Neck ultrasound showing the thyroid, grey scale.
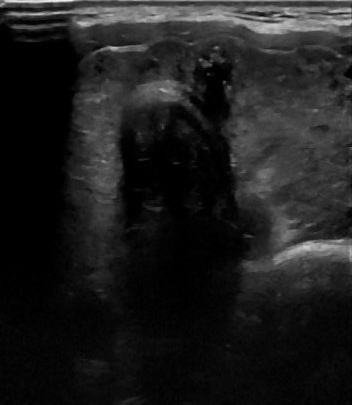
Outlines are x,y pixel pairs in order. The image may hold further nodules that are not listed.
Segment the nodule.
[208,45,202,48,194,64,191,82,199,86,206,97,211,101,217,103,224,103,231,100,235,80,234,63,228,56,224,47,218,45]
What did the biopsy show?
Cytology from needle biopsy was malignant.